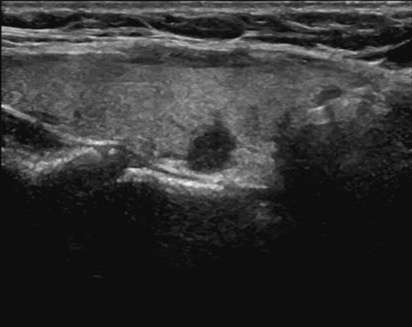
Thyroid sonogram, B-mode.
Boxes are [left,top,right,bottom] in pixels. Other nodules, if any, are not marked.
Biopsy-proven malignant nodule at [182,117,237,175].